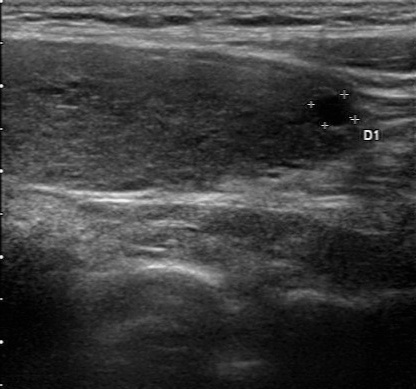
Thyroid sonogram, B-mode.
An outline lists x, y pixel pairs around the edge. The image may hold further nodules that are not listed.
{"nodules": [{"outline": [304, 113, 311, 123, 330, 128, 348, 128, 356, 124, 358, 110, 355, 102, 344, 93, 325, 92, 313, 97]}], "recorded_diagnosis": "malignant"}